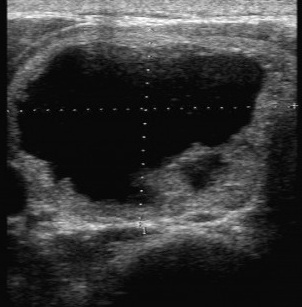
B-mode ultrasound of the thyroid.
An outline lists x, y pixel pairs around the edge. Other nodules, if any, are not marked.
{"nodules": [{"outline": [20, 66, 8, 101, 11, 164, 37, 205, 54, 218, 120, 230, 210, 224, 230, 216, 260, 179, 280, 80, 275, 57, 250, 36, 74, 28, 53, 35]}], "biopsy": "benign"}